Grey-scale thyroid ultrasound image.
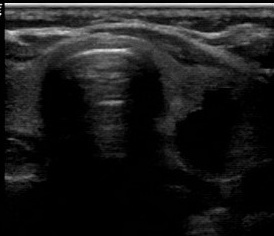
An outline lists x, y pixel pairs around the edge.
Location: [221, 80, 206, 82, 200, 99, 188, 105, 183, 114, 175, 119, 172, 126, 176, 151, 186, 170, 204, 178, 221, 178, 227, 169, 231, 151, 245, 122, 254, 117, 250, 101, 240, 89]
Cytology: benign